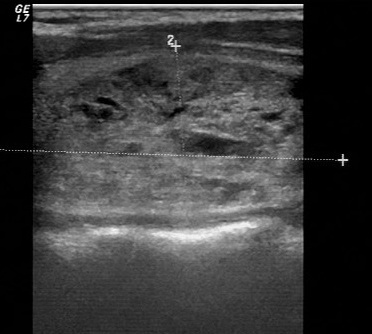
Thyroid sonogram, B-mode.
The image carries calipers.
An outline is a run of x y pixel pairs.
There is a thyroid nodule at 293 87 269 69 190 51 98 80 59 101 38 128 42 211 62 225 173 225 277 211 294 201 301 181 301 121. Its width is about two thirds of the image's. It was benign on biopsy.